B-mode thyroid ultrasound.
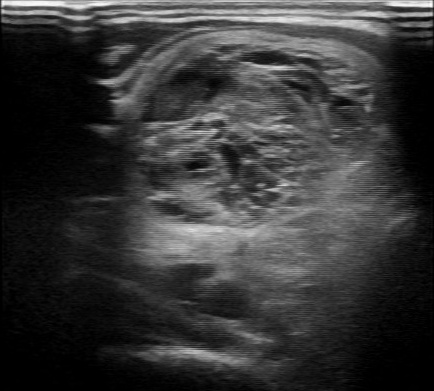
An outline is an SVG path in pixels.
Findings: The nodule is at M372 67L319 49L252 42L198 47L163 61L145 77L126 123V165L137 196L166 217L199 226L260 225L319 197L356 173L376 142L380 87Z. It spans about three fifths of the image width.
Cytology: benign.